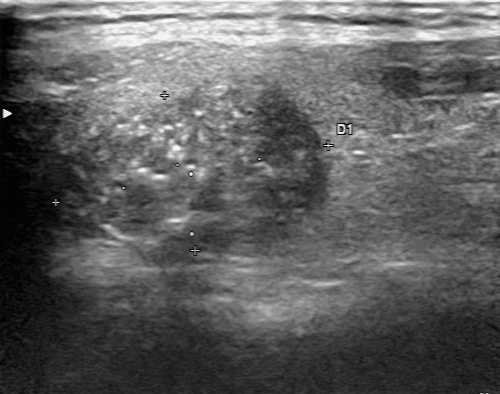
B-mode ultrasound of the thyroid.
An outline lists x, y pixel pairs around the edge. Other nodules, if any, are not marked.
{"nodules": [{"outline": [325, 124, 281, 78, 211, 64, 189, 83, 133, 102, 60, 145, 48, 190, 51, 221, 67, 236, 127, 249, 161, 272, 201, 264, 247, 267, 299, 252, 323, 232, 330, 202]}], "biopsy": "malignant"}